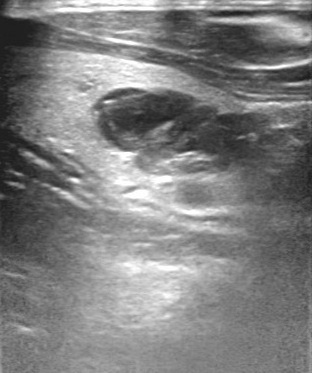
Thyroid sonogram, B-mode.
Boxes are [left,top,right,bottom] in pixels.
There is a thyroid nodule at [91,87,280,175]. Needle biopsy: benign.